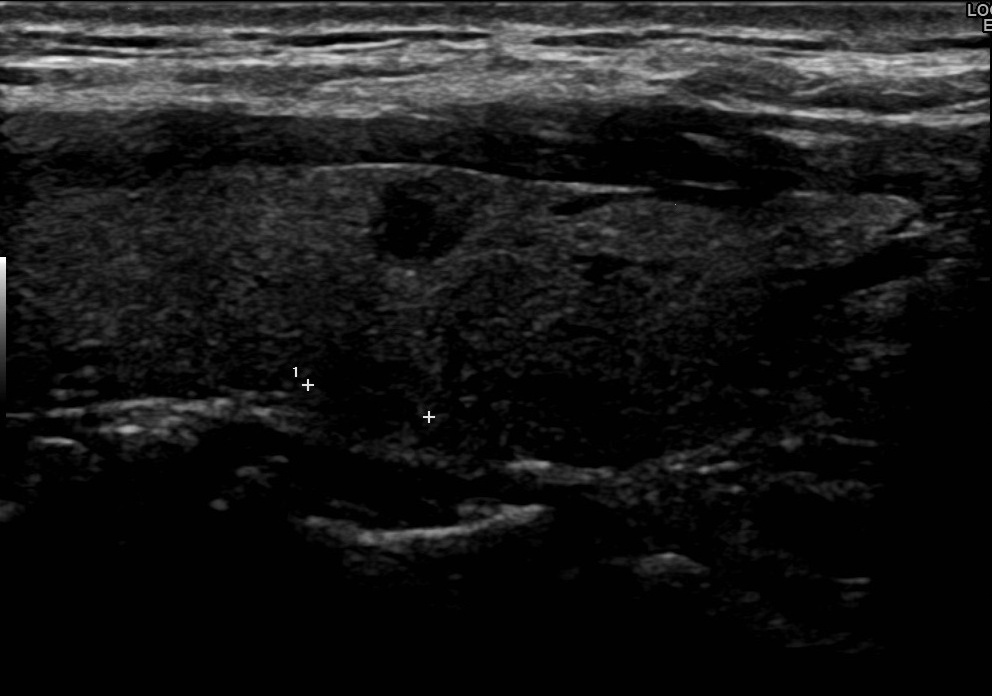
Grey-scale thyroid ultrasound image.
Calipers have been placed.
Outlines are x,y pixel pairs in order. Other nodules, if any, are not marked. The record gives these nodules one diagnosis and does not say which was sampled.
nodule 1: [317,357,309,380,319,408,350,444,377,444,402,434,419,419,434,384,419,364,385,355,372,336,343,336]
nodule 2: [493,181,436,168,408,179,378,185,373,211,360,223,367,246,400,259,439,264,467,242,477,211,493,194]
diagnosis: malignant (for the image as a whole)